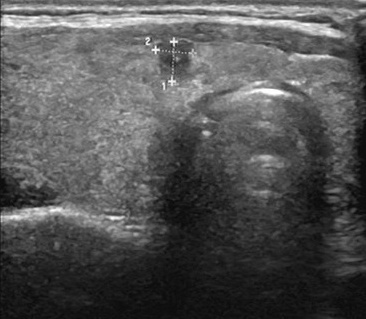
Grey-scale thyroid ultrasound image.
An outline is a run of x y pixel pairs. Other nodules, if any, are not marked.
nodule: 161 38 155 47 155 53 157 63 162 70 168 73 179 74 185 71 195 61 197 57 197 48 193 40 180 36
biopsy: benign